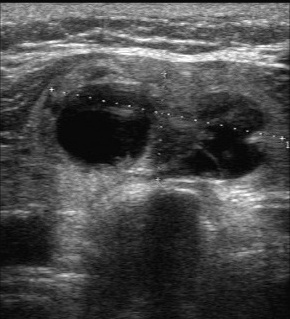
B-mode ultrasound of the thyroid.
The image carries calipers.
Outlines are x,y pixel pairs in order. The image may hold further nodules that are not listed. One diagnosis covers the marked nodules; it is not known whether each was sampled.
Findings: There are two marked nodules (left to right): [137,77,117,73,94,74,70,80,52,96,43,130,54,155,73,174,120,172,141,167,147,151,157,94]; [257,86,222,76,199,83,164,121,160,165,199,179,231,181,257,168,269,149,271,133,269,107].
Recorded diagnosis: benign, recorded for the image as a whole.